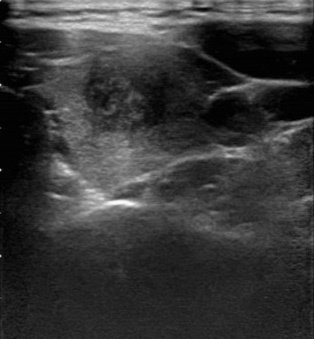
Thyroid sonogram, B-mode.
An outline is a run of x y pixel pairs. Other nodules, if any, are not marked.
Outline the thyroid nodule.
193 49 154 39 95 47 79 90 86 107 80 115 88 127 81 141 119 133 128 147 136 147 159 127 197 115 206 103 208 77
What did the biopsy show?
Malignant.